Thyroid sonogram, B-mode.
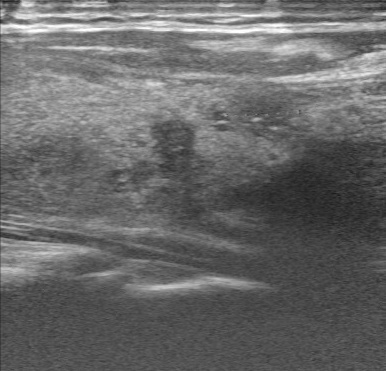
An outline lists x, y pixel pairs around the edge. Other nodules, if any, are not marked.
nodule: [149, 121, 147, 131, 156, 142, 147, 157, 108, 171, 114, 193, 135, 192, 139, 213, 159, 219, 189, 224, 215, 212, 219, 200, 200, 183, 214, 162, 198, 153, 200, 128, 177, 116]
biopsy: malignant